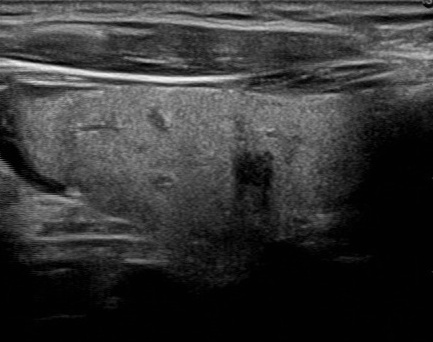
B-mode ultrasound of the thyroid.
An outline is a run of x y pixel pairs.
Location: 270 149 256 151 253 153 246 154 241 158 237 168 237 174 239 182 246 189 263 188 273 176 276 168 275 155
Diagnosis: malignant